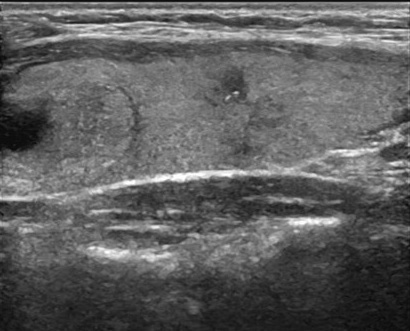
B-mode ultrasound of the thyroid.
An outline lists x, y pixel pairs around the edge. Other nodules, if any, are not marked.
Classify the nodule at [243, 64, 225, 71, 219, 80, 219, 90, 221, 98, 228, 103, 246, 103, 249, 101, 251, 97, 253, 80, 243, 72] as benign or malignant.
Malignant.